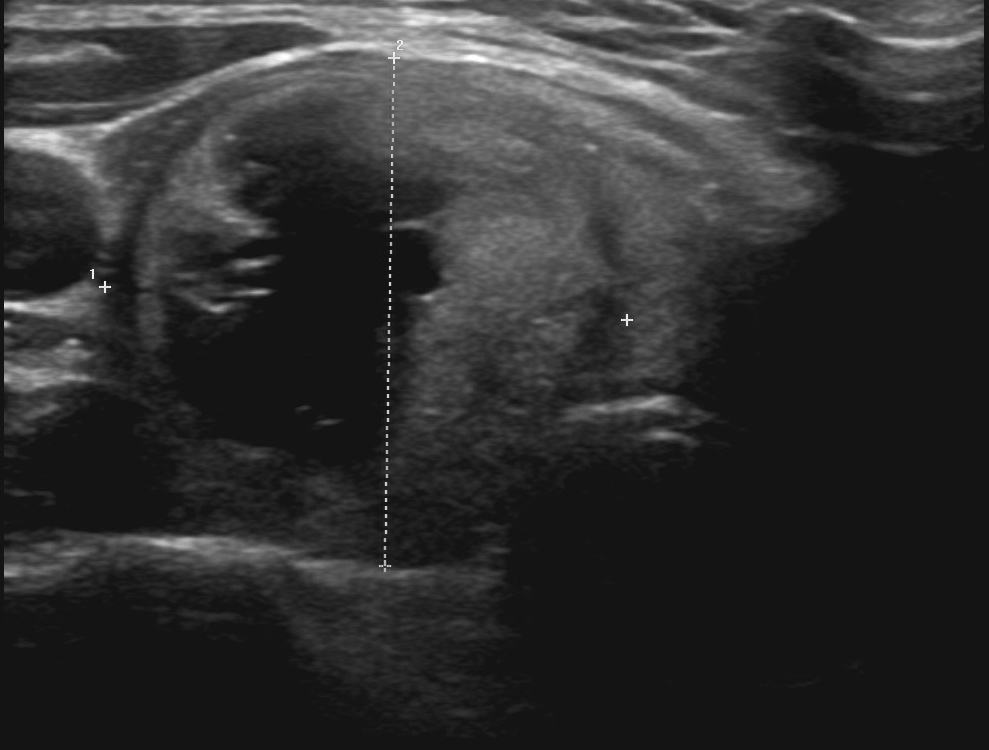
B-mode ultrasound of the thyroid.
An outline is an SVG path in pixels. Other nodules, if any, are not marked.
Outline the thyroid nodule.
M481 80L373 68L287 81L194 118L145 160L118 260L130 392L175 472L232 526L366 565L438 547L491 519L557 410L610 381L632 336L614 196L588 140L553 107Z
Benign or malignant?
It was benign on biopsy.